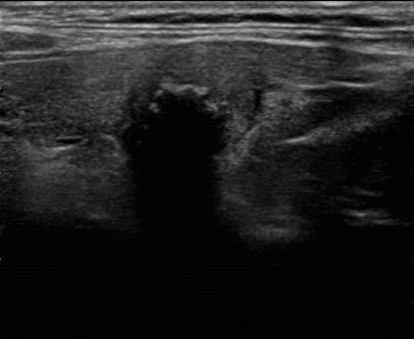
Neck ultrasound showing the thyroid, grey scale.
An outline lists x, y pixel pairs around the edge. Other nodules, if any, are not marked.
Biopsy-proven benign nodule at [105, 122, 115, 144, 140, 154, 215, 157, 225, 153, 228, 148, 235, 106, 201, 80, 182, 72, 160, 70, 131, 82, 128, 93].